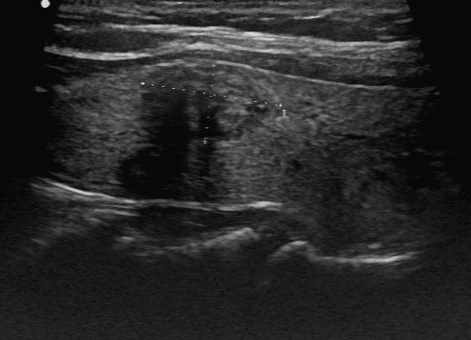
Grey-scale thyroid ultrasound image.
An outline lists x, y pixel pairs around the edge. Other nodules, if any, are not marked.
{"nodules": [{"outline": [140, 85, 140, 102, 150, 121, 190, 140, 234, 141, 252, 136, 267, 128, 280, 110, 279, 94, 266, 77, 255, 71, 221, 63, 158, 66, 146, 73]}], "biopsy": "benign"}